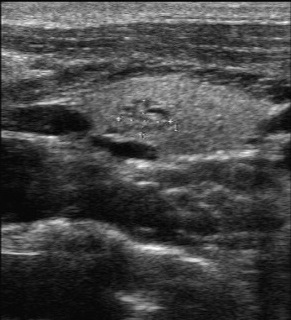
B-mode ultrasound of the thyroid.
Calipers have been placed.
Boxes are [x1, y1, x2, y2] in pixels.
Location: [109, 96, 174, 134]
Cytology: malignant